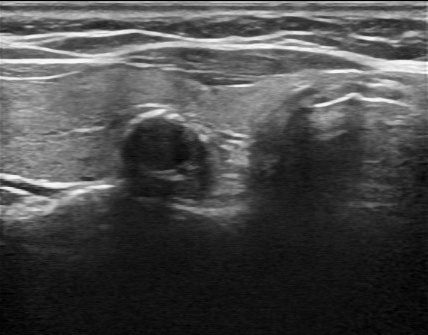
B-mode ultrasound of the thyroid.
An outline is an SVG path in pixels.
A thyroid nodule, benign on biopsy, at M114 107L102 125L101 158L107 177L121 181L120 193L167 198L183 207L233 208L244 198L254 142L251 131L213 122L202 111L200 103L187 99L146 97Z.